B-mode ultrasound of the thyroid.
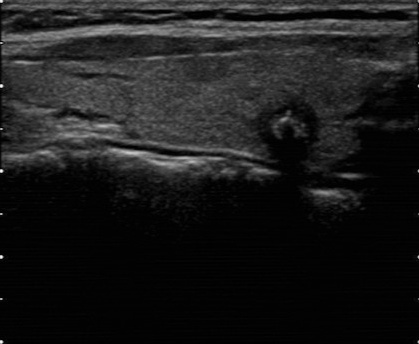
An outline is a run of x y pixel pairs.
A nodule is marked at 262 104 254 121 266 156 281 163 311 164 321 134 322 122 319 111 305 98 297 94. It spans about a sixth of the image width. Cytology from needle biopsy was malignant.